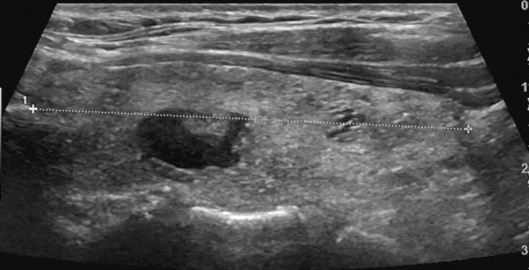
B-mode thyroid ultrasound.
Calipers have been placed.
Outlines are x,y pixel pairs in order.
Nodule: [133,126,134,144,146,159,186,170,234,168,249,158,256,144,253,120,226,108,184,107,141,113]
Biopsy result: benign